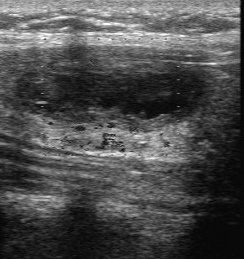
B-mode thyroid ultrasound.
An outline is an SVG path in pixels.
Findings: Thyroid nodule: M17 88L18 104L43 117L65 122H120L156 127L172 124L197 112L207 103L210 83L204 72L190 67L47 62L22 75Z. Its width is about three quarters of the image's.
Cytology: benign.